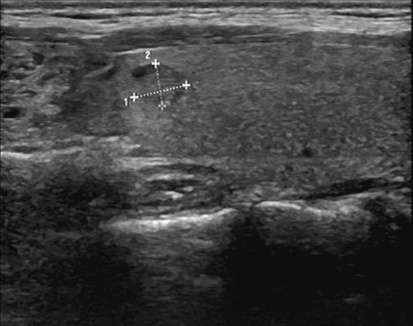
B-mode thyroid ultrasound.
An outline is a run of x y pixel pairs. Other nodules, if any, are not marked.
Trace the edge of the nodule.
137 72 128 91 136 106 147 109 163 110 173 105 182 93 182 80 176 69 150 69
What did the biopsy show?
Benign.